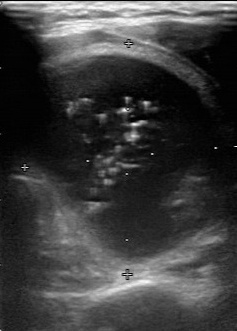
Neck ultrasound showing the thyroid, grey scale.
The image carries calipers.
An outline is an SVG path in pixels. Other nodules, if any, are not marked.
There is a thyroid nodule at M45 63L27 92L32 162L108 261L140 264L225 221L237 195V145L225 115L193 85L153 58L124 51Z. Cytology from needle biopsy was benign.